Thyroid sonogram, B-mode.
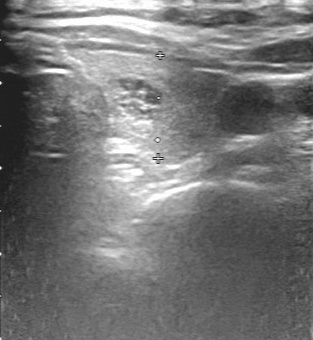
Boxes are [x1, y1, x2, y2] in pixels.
Location: [109, 79, 164, 121]
Cytology: benign